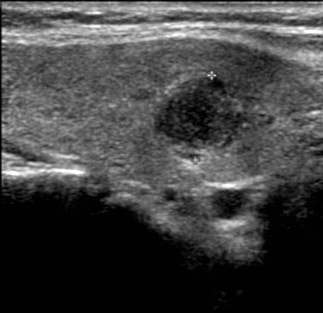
Thyroid sonogram, B-mode.
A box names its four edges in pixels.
Biopsy-proven malignant nodule at left=149, top=71, right=250, bottom=167.